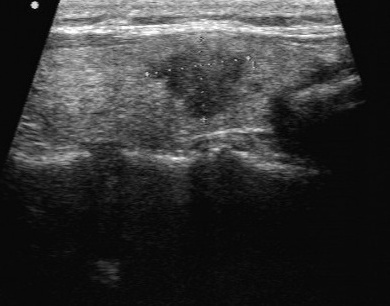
B-mode thyroid ultrasound.
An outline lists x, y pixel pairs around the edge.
Findings: A focal thyroid nodule is seen at [256, 51, 235, 51, 230, 48, 228, 41, 204, 36, 193, 38, 187, 46, 145, 61, 148, 77, 165, 83, 171, 97, 183, 103, 181, 117, 219, 118, 236, 111, 237, 87, 244, 78, 250, 55]. It spans about a quarter of the image width.
Cytology: malignant.